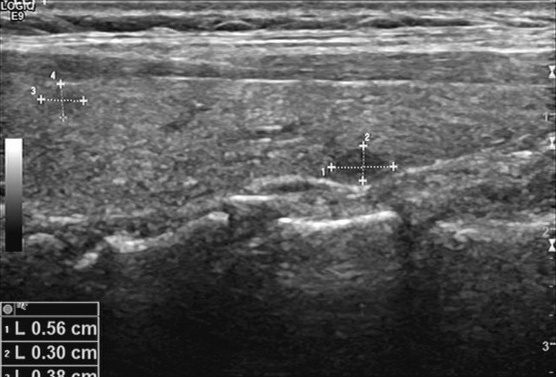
B-mode ultrasound of the thyroid.
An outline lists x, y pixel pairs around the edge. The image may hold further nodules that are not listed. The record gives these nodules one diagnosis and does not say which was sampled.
{"nodules": [{"outline": [38, 89, 38, 109, 45, 115, 66, 121, 83, 111, 87, 104, 87, 95, 84, 89, 80, 86, 54, 83, 46, 84]}, {"outline": [329, 169, 333, 178, 343, 183, 353, 185, 382, 181, 392, 176, 395, 170, 392, 163, 384, 156, 375, 151, 365, 148, 352, 148, 341, 152, 333, 159]}], "recorded_diagnosis": "benign"}